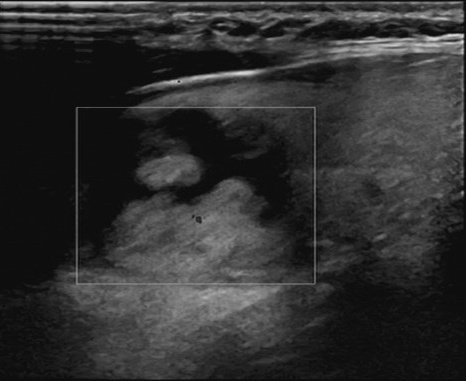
Still image from a thyroid ultrasound examination.
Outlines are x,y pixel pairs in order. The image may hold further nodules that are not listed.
A focal thyroid nodule is seen at [65,187,61,224,68,241,90,265,116,275,205,286,303,280,315,256,313,208,301,155,287,131,260,113,200,107,133,111,93,138]. Biopsy result: benign.